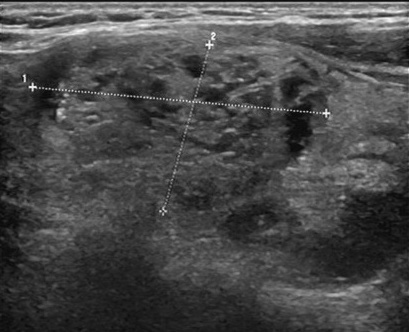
Thyroid sonogram, B-mode.
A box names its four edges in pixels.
Finding: Thyroid nodule: left=26, top=45, right=326, bottom=214.
Biopsy outcome: malignant.